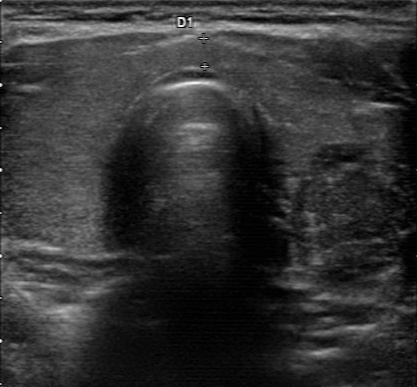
Still image from a thyroid ultrasound examination.
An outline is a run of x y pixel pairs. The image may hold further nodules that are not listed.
There is a thyroid nodule at 372 141 341 140 326 144 314 154 295 201 294 256 298 264 325 272 375 271 393 265 404 253 413 219 409 186 397 160. Needle biopsy: malignant.